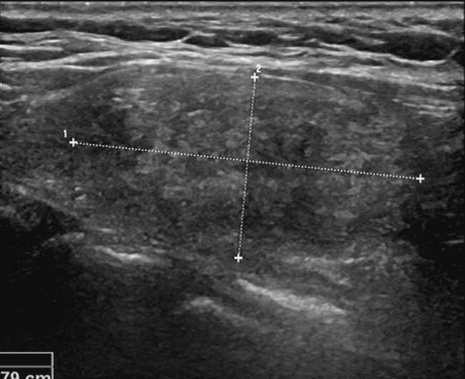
B-mode ultrasound of the thyroid.
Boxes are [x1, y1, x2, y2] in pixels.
Thyroid nodule: [72, 71, 418, 264]. Its width is about three quarters of the image's. Biopsy result: benign.